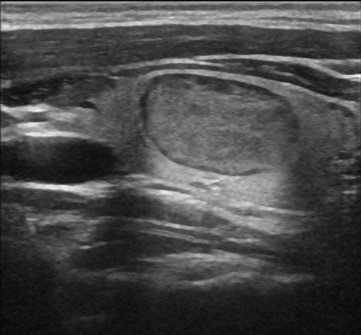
Neck ultrasound showing the thyroid, grey scale.
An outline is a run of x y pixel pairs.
Finding: A nodule is marked at 147 89 142 126 153 147 177 164 222 177 249 178 276 167 294 152 299 124 283 96 232 77 175 71 155 78. It spans about two fifths of the image width.
Biopsy outcome: benign.